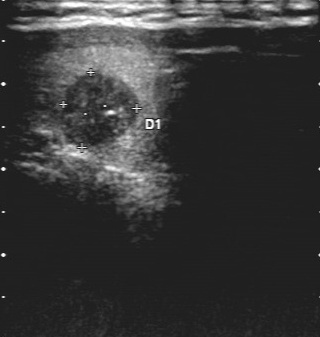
Thyroid sonogram, B-mode.
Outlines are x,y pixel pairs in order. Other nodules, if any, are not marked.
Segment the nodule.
[101,69,74,75,76,80,67,85,59,107,60,130,65,143,74,145,100,158,116,146,139,112,139,97,134,88,123,78]
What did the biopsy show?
Malignant.